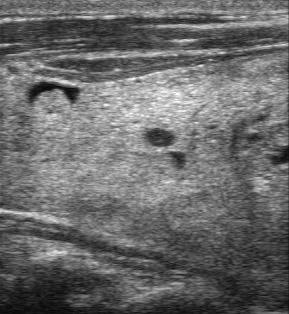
Neck ultrasound showing the thyroid, grey scale.
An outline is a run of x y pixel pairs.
Findings: A focal thyroid nodule is seen at 143 131 143 135 147 142 154 146 173 146 175 145 178 138 173 129 155 125 148 125.
Recorded diagnosis: benign.